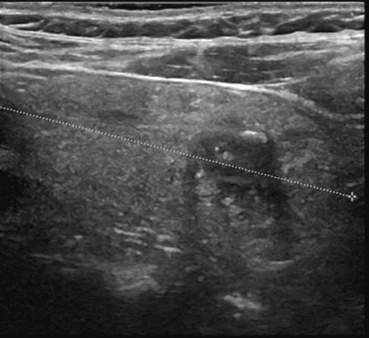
Thyroid sonogram, B-mode.
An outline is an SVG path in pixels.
Thyroid nodule: M192 132L183 150V214L186 241L199 262L235 272L261 271L284 264L285 193L272 134L258 127Z. It was benign on biopsy.